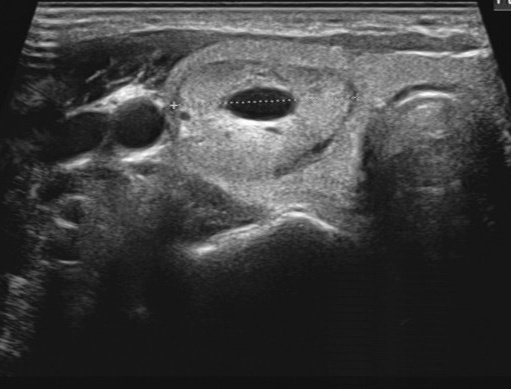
Thyroid sonogram, B-mode.
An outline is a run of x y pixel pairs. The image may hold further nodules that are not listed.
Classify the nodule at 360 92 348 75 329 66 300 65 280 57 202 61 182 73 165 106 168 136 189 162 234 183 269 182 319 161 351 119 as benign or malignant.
Benign.